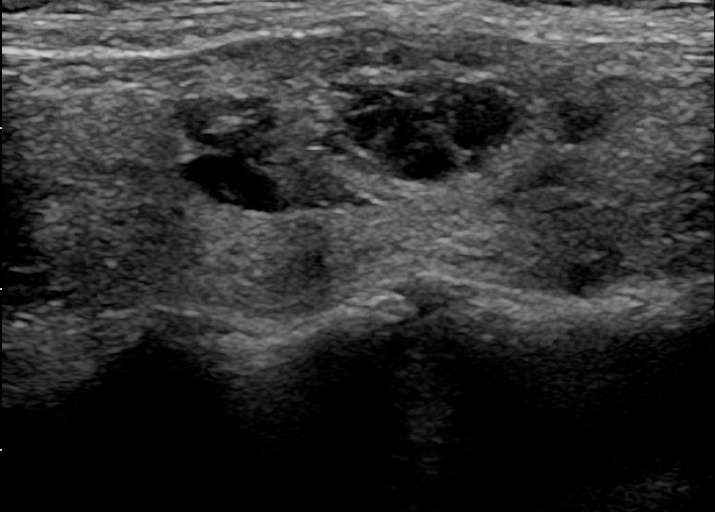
Still image from a thyroid ultrasound examination.
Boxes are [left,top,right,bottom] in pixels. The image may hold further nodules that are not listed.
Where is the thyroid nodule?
[171,41,522,212]
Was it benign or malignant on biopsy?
Benign.